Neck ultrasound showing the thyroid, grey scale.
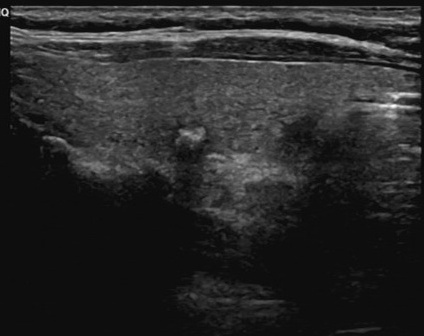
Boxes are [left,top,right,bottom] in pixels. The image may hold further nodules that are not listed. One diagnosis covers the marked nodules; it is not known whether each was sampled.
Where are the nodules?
Two nodules are marked, from left to right: [175,121,214,154]; [275,111,360,163].
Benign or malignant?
One diagnosis is recorded for this image: benign.